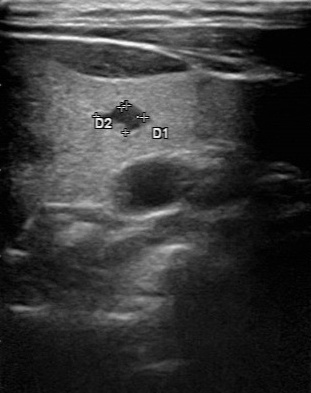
Neck ultrasound showing the thyroid, grey scale.
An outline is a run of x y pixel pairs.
Benign nodule: 152 121 152 116 144 108 129 99 120 101 111 109 93 111 93 119 107 124 115 124 127 132 132 132 150 124. It spans about a fifth of the image width.